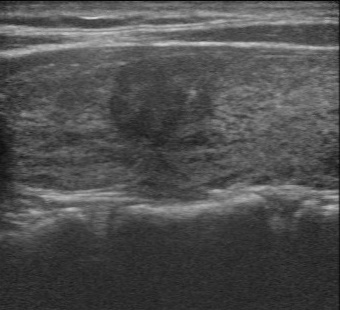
Still image from a thyroid ultrasound examination.
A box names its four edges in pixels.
The nodule is at left=107, top=51, right=228, bottom=152. Cytology from needle biopsy was malignant.